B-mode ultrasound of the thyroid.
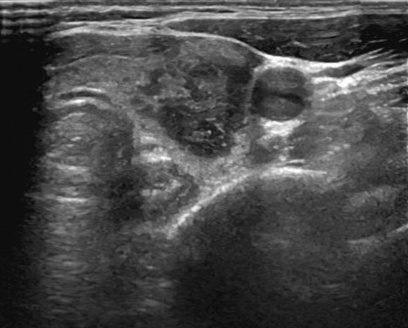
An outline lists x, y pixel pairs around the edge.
Nodule: [123, 85, 120, 93, 141, 129, 174, 145, 177, 151, 199, 158, 223, 159, 231, 155, 239, 135, 255, 124, 252, 114, 255, 75, 251, 66, 230, 61, 219, 54, 185, 53, 146, 68, 143, 82, 134, 79]
Biopsy result: malignant